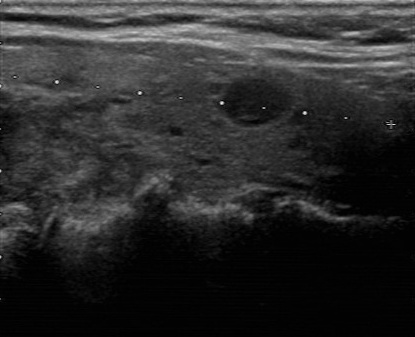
Still image from a thyroid ultrasound examination.
Calipers have been placed.
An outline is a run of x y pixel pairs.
A nodule is marked at 219 96 221 106 230 120 245 127 266 127 278 123 292 108 289 94 266 83 230 82 223 88. It spans about a sixth of the image width. Cytology from needle biopsy was benign.